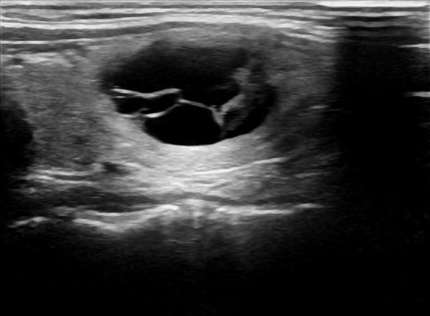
Thyroid sonogram, B-mode.
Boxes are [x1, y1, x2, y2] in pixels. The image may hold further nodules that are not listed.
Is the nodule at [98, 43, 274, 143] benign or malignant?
Benign.